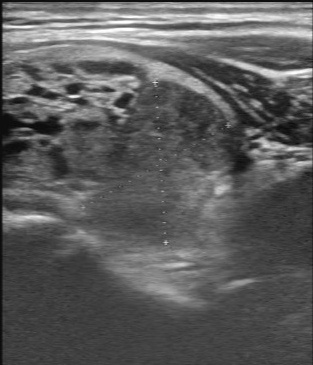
Neck ultrasound showing the thyroid, grey scale.
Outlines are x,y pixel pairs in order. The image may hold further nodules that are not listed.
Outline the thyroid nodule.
[0,60,1,211,71,222,130,257,170,257,221,240,246,200,255,165,241,117,125,57,19,53]
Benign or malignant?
Biopsy result: malignant.